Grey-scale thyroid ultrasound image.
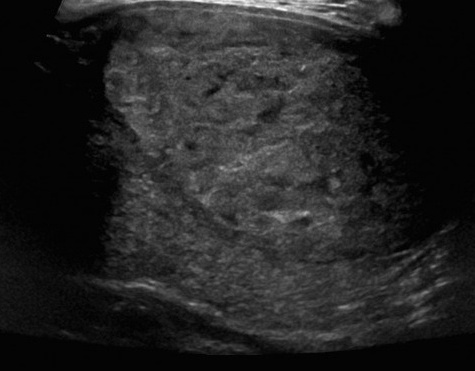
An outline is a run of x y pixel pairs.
A nodule is marked at 112 19 101 50 105 90 156 181 210 240 292 267 393 261 432 243 451 194 442 144 414 90 365 44 295 17 146 7. Benign on needle biopsy.